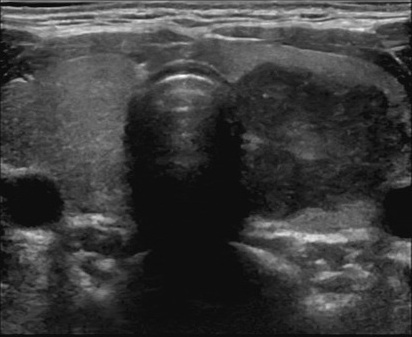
B-mode thyroid ultrasound.
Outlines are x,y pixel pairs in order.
There is a thyroid nodule at [241,78,235,90,236,132,246,189,262,217,288,220,367,196,387,183,404,155,401,118,387,94,374,86,280,64,257,66]. It was malignant on biopsy.